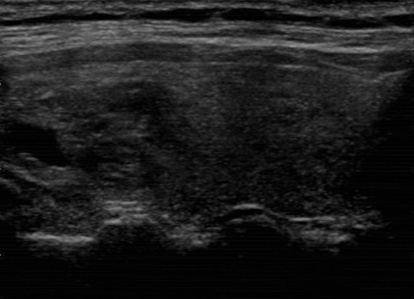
Thyroid sonogram, B-mode.
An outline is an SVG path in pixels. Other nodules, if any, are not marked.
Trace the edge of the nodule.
M10 99L7 121L13 142L33 162L49 170L122 189H145L161 185L180 172L187 157L191 124L162 87L139 82L49 83L21 88Z
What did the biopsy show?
Benign on needle biopsy.